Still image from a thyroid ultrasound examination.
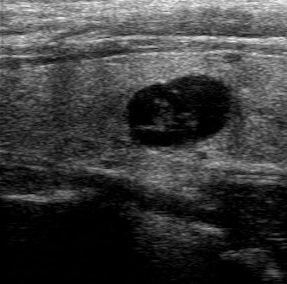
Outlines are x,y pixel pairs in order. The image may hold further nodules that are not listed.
A thyroid nodule, benign on biopsy, at [226,76,211,73,189,74,157,80,131,91,123,111,130,145,139,149,190,149,209,141,226,125,234,111,235,94].